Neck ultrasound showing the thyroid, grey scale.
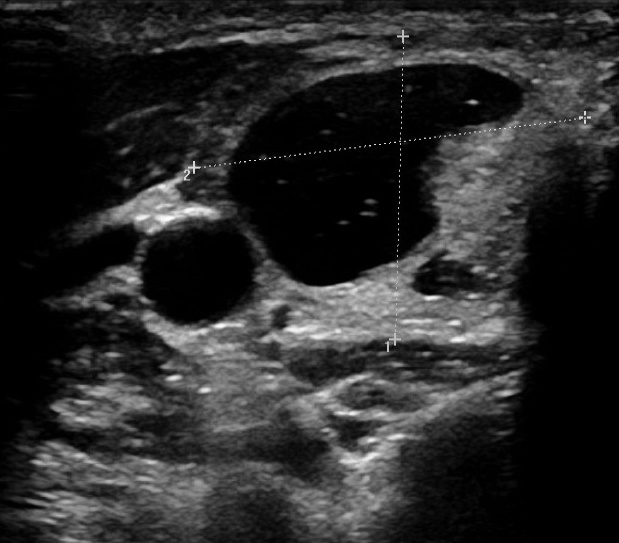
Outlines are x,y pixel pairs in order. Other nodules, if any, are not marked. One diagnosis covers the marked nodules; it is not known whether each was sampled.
There are two marked nodules (left to right): [518,72,482,58,407,58,325,75,234,124,223,198,274,282,302,295,341,296,425,256,506,175,523,109]; [495,278,492,265,476,254,448,253,432,256,392,290,415,303,431,306,465,305,479,301,492,291]. The diagnosis recorded for this image is benign.